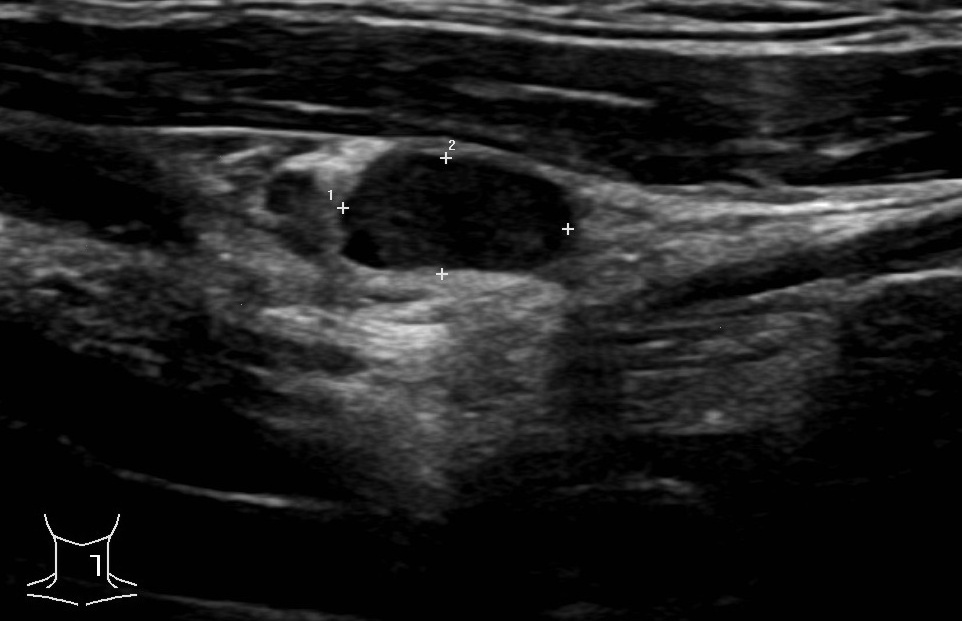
Grey-scale thyroid ultrasound image.
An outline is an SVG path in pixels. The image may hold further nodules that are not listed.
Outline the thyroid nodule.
M256 195L259 219L276 245L346 267L537 273L584 243L591 222L579 197L557 178L472 148L387 146L360 162L273 169Z
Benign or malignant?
Benign.